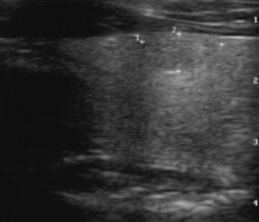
Grey-scale thyroid ultrasound image.
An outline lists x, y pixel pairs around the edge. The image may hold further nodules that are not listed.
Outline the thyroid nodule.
[117, 38, 109, 66, 109, 111, 115, 130, 125, 142, 147, 153, 192, 161, 232, 161, 250, 152, 259, 133, 257, 52, 215, 36, 178, 29, 139, 30]
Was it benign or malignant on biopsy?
Benign.